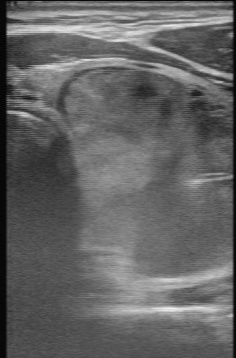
Neck ultrasound showing the thyroid, grey scale.
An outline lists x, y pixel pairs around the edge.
Biopsy-proven benign nodule at [64, 90, 65, 125, 72, 139, 84, 148, 205, 147, 224, 139, 231, 126, 225, 104, 209, 92, 163, 73, 134, 68, 96, 69, 72, 78]. Its width is about two thirds of the image's.